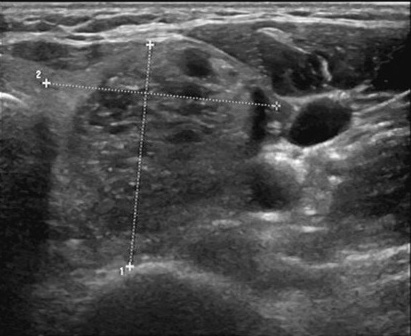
Grey-scale thyroid ultrasound image.
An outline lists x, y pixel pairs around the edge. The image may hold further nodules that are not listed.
Biopsy-proven malignant nodule at [254, 80, 214, 51, 184, 45, 131, 55, 78, 98, 63, 114, 65, 128, 85, 176, 105, 201, 178, 208, 209, 196, 254, 153, 267, 117, 266, 98].